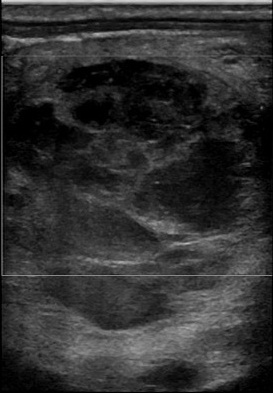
Ultrasound image of the thyroid gland.
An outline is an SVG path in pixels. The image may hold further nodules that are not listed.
Benign nodule (needle biopsy): M0 55V269L8 279L101 332H123L206 298L268 247L273 149L253 99L175 60Z.